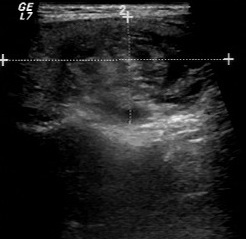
B-mode ultrasound of the thyroid.
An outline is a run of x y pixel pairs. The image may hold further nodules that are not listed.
Findings: Thyroid nodule: 233 60 225 46 206 31 182 21 140 14 37 24 9 41 1 54 6 75 23 93 112 130 155 128 199 108 226 83.
Cytology: benign.